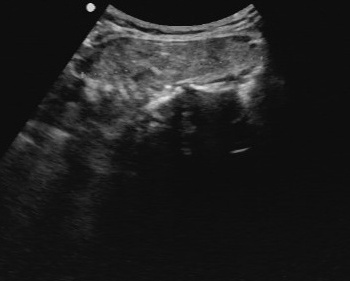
B-mode thyroid ultrasound.
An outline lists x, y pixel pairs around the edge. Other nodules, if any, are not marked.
A thyroid nodule, benign on biopsy, at [266, 53, 257, 39, 246, 35, 203, 40, 123, 36, 88, 48, 75, 59, 73, 67, 75, 73, 84, 77, 153, 88, 236, 72, 264, 59].